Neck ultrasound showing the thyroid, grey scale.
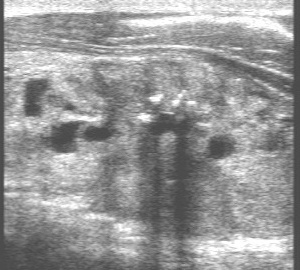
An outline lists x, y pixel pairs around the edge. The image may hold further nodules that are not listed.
{"nodules": [{"outline": [26, 74, 23, 124, 49, 149, 61, 153, 144, 137, 169, 137, 210, 155, 237, 159, 288, 148, 283, 99, 260, 77, 202, 55, 172, 50, 55, 53]}], "biopsy": "benign"}